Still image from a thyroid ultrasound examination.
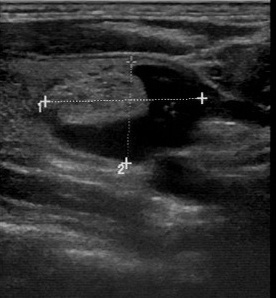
The image carries calipers.
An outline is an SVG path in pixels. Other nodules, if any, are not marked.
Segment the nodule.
M45 87L41 120L54 136L76 151L131 163L151 160L196 142L211 116L213 101L206 83L191 71L151 56L81 57L62 65Z
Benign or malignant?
Benign.